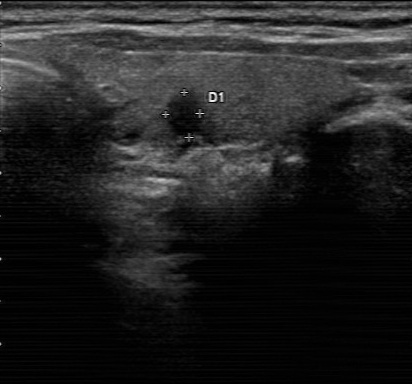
Neck ultrasound showing the thyroid, grey scale.
Calipers are visible.
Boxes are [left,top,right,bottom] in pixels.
Thyroid nodule: [164,78,220,158]. It was malignant on biopsy.